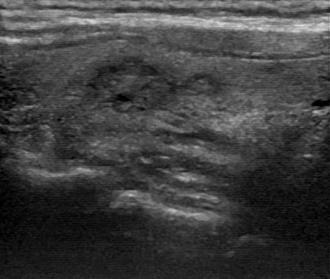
B-mode thyroid ultrasound.
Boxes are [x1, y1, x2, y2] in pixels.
Location: [82, 57, 219, 119]
Cytology: benign